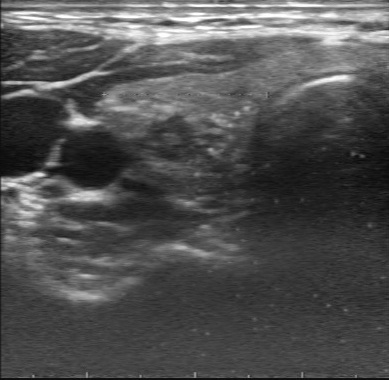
Still image from a thyroid ultrasound examination.
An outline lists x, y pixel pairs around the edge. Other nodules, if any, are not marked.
{"nodules": [{"outline": [92, 103, 95, 123, 124, 144, 128, 153, 168, 176, 186, 181, 217, 181, 234, 173, 249, 154, 260, 114, 251, 88, 194, 85, 169, 79, 119, 84]}], "biopsy": "malignant"}